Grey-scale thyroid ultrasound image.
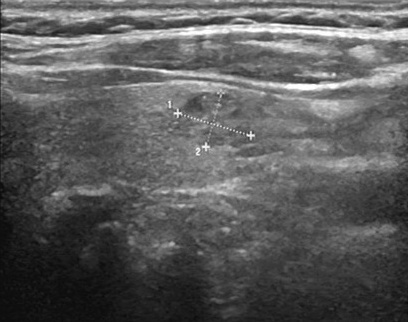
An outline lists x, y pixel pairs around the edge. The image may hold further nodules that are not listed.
{"nodules": [{"outline": [181, 110, 182, 130, 187, 141, 200, 147, 245, 144, 249, 137, 241, 104, 233, 95, 214, 90, 199, 90]}], "biopsy": "benign"}